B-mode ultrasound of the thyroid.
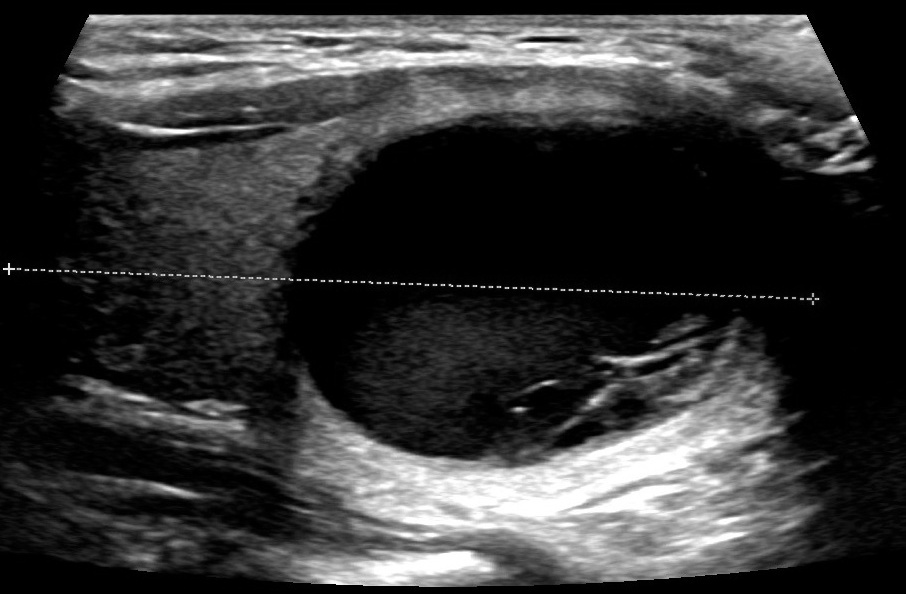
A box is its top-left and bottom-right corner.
nodule: (274, 112), (835, 471)
biopsy: benign